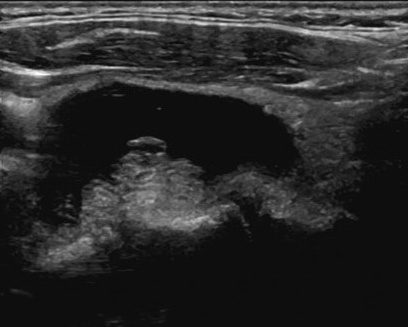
B-mode thyroid ultrasound.
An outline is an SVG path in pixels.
Findings: A focal thyroid nodule is seen at M15 207L55 239L71 242L146 214L205 211L232 196L278 191L303 170L306 139L270 102L104 77L40 106L31 162Z.
Cytology: benign.